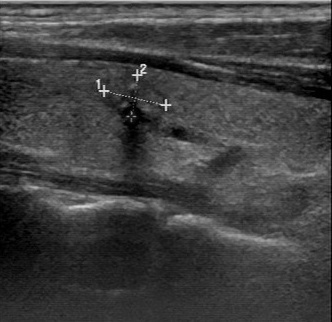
B-mode ultrasound of the thyroid.
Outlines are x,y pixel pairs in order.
Benign nodule (needle biopsy): [93,78,89,84,90,97,121,127,137,129,153,125,161,121,167,113,168,104,166,96,152,73,143,67,119,69]. It spans about a quarter of the image width.